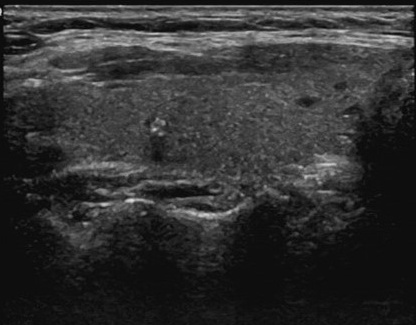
Thyroid sonogram, B-mode.
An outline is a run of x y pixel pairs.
Thyroid nodule: 155 113 147 119 147 127 150 132 156 135 164 134 172 125 172 120 161 113. The diagnosis on record is benign.